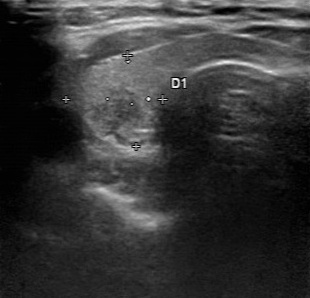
Neck ultrasound showing the thyroid, grey scale.
Calipers have been placed.
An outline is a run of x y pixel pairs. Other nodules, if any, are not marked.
Location: 129 84 116 84 98 92 91 98 89 102 88 119 93 134 99 137 108 138 111 136 128 133 144 122 145 114 141 99 137 91
Cytology: benign